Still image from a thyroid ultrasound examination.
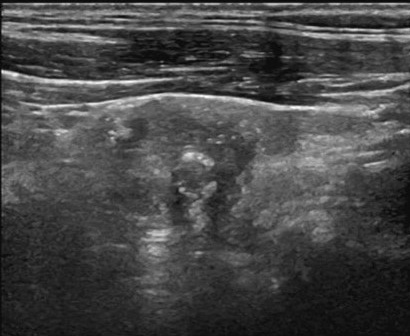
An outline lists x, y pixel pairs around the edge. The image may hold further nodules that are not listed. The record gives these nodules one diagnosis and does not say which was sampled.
Finding: One lobed outline is marked, which may hold touching nodules: [182, 147, 169, 174, 169, 184, 180, 195, 184, 203, 187, 223, 190, 229, 207, 231, 214, 218, 207, 205, 221, 186, 215, 149, 200, 146].
Diagnosis on record: malignant, recorded for the image as a whole.